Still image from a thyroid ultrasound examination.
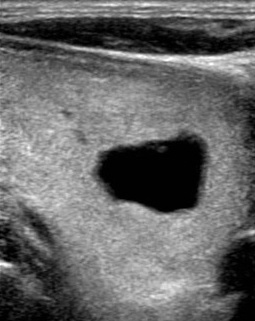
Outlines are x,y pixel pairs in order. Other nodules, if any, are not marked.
nodule: [211,150,196,131,186,127,169,137,157,140,119,141,104,149,95,166,100,180,116,200,168,218,197,212,206,192]
biopsy: benign